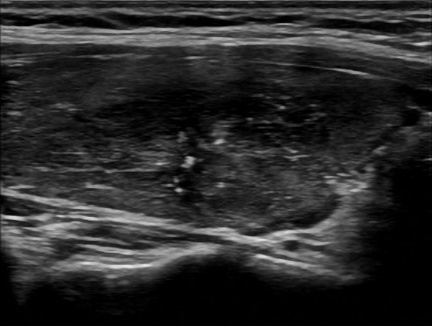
Thyroid sonogram, B-mode.
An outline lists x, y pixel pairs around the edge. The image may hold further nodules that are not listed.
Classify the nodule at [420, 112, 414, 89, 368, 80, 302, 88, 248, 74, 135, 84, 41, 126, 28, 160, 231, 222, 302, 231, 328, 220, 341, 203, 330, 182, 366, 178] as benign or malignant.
Malignant.